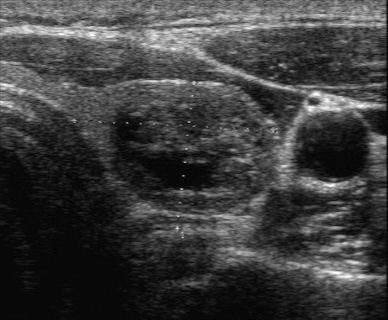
Grey-scale thyroid ultrasound image.
Calipers have been placed.
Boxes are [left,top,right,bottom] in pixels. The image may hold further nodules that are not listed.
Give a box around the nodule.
[104,84,274,205]
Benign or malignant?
Benign.